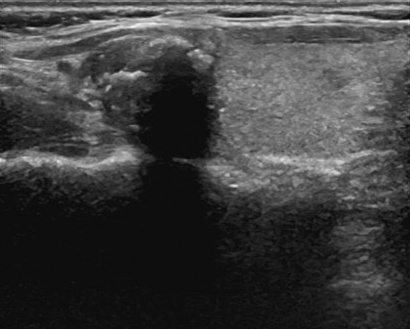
B-mode ultrasound of the thyroid.
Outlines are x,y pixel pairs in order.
Thyroid nodule: [226,27,216,25,188,34,126,32,90,48,77,65,55,60,54,67,67,78,70,92,83,90,86,102,101,113,89,154,111,157,117,150,131,147,151,164,211,164,227,142,230,109,221,78,229,56]. Cytology from needle biopsy was malignant.